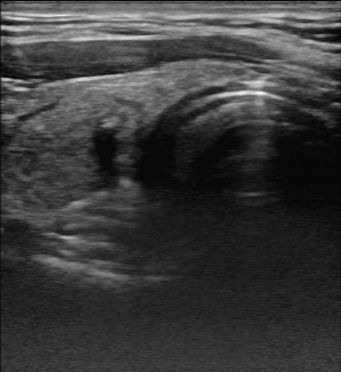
B-mode thyroid ultrasound.
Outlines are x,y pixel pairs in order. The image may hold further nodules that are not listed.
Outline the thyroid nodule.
[100,126,92,136,92,141,95,151,96,161,100,171,108,172,113,159,114,127]
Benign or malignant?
Recorded diagnosis: malignant.